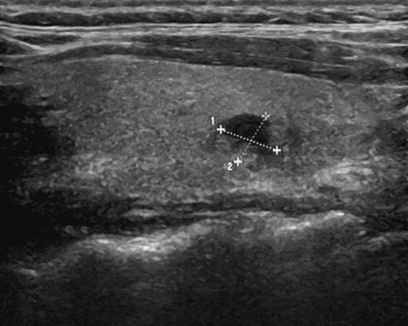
Neck ultrasound showing the thyroid, grey scale.
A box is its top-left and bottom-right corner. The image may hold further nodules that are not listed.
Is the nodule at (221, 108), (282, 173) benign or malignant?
Benign on needle biopsy.